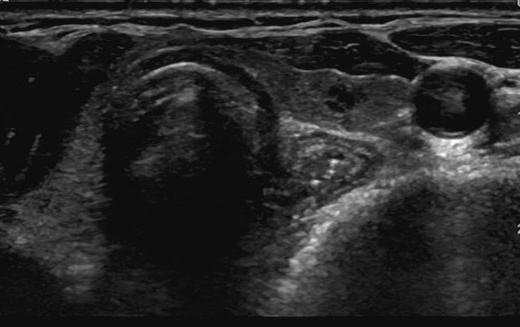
Thyroid sonogram, B-mode.
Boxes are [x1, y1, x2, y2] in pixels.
A nodule is marked at [323, 76, 368, 115]. It is recorded as malignant.